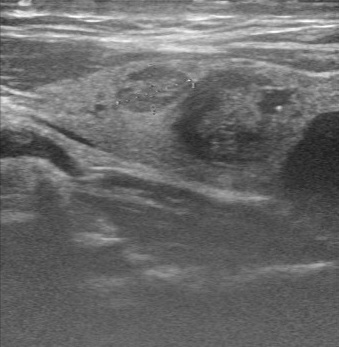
Still image from a thyroid ultrasound examination.
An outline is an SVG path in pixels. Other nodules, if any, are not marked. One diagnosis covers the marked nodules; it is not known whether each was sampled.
One lobed outline is marked, which may hold touching nodules: M306 111V93L270 62L250 54L225 56L193 79L170 63L135 58L115 65L104 82L105 98L117 112L157 115L180 97L165 120L175 153L203 171L240 181L269 173L286 158Z. The diagnosis recorded for this image is benign.